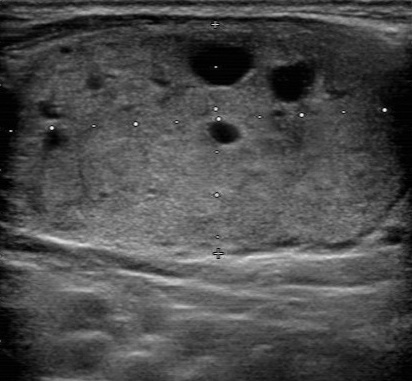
Grey-scale thyroid ultrasound image.
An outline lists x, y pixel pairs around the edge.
Nodule: [23, 65, 17, 119, 29, 200, 74, 233, 189, 253, 342, 244, 368, 229, 394, 182, 399, 140, 385, 62, 333, 31, 278, 20, 72, 29, 37, 45]
Biopsy result: benign